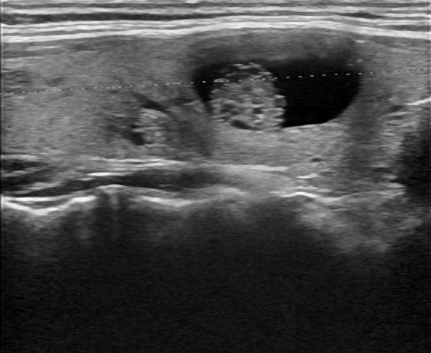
Neck ultrasound showing the thyroid, grey scale.
Calipers are visible.
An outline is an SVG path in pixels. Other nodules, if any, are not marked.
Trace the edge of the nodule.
M178 55L184 87L214 125L265 136L333 121L366 90V54L347 31L221 34L191 41Z
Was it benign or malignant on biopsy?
Benign.